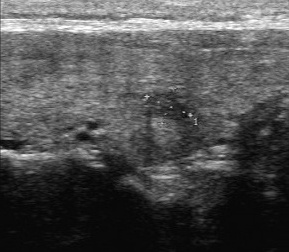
Still image from a thyroid ultrasound examination.
Calipers are visible.
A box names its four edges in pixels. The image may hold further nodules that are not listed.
A thyroid nodule, benign on biopsy, at left=130, top=85, right=211, bottom=169.